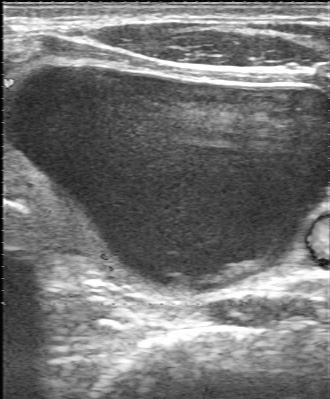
B-mode thyroid ultrasound.
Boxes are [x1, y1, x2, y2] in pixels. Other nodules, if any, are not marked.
{"nodules": [{"box": [5, 62, 330, 295]}], "biopsy": "benign"}